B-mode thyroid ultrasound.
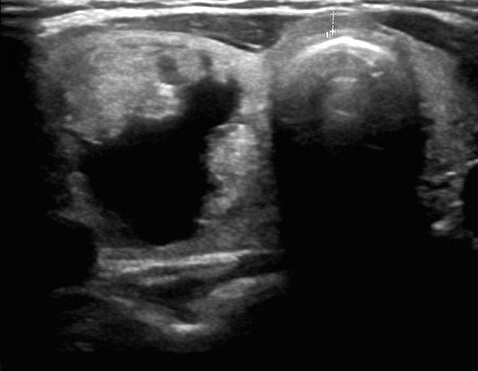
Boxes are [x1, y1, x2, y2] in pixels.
nodule: [61, 44, 262, 246]
biopsy: benign